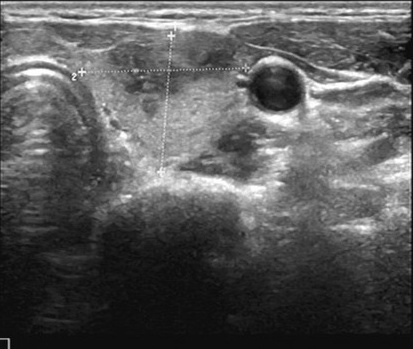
Still image from a thyroid ultrasound examination.
Calipers have been placed.
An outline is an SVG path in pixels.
Nodule: M108 56L111 73L129 103L148 116L157 114L199 81L231 76L247 62L242 49L228 39L131 40L115 46Z
Biopsy result: benign